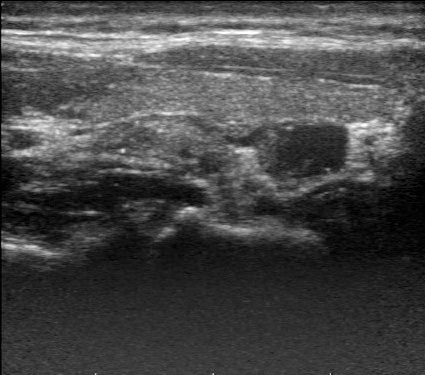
Thyroid sonogram, B-mode.
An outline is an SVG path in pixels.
Location: M343 125L326 113H288L263 120L251 131L248 148L262 171L276 180L295 181L327 177L346 166L348 138Z
Cytology: malignant